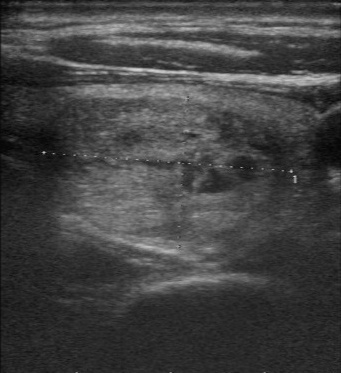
Thyroid sonogram, B-mode.
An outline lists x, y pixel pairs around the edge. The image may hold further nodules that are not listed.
{"nodules": [{"outline": [43, 142, 46, 197, 100, 230, 138, 242, 188, 245, 225, 238, 264, 217, 289, 188, 290, 157, 279, 138, 226, 105, 186, 96, 92, 99, 55, 119]}], "biopsy": "benign"}